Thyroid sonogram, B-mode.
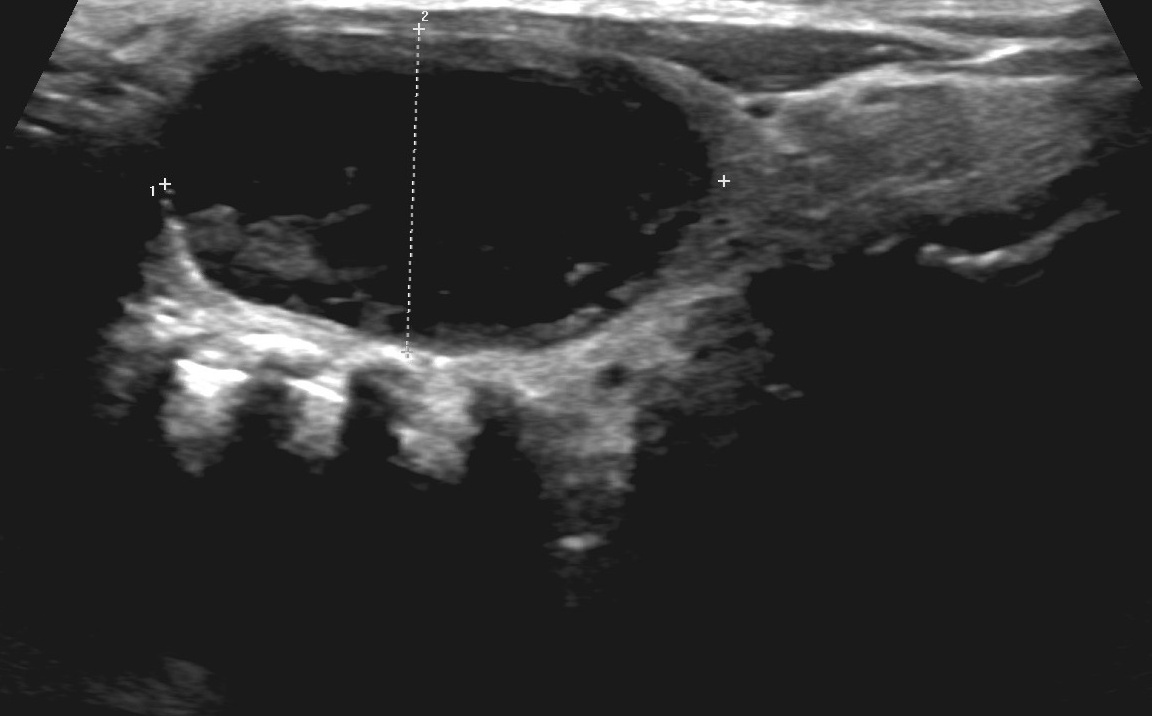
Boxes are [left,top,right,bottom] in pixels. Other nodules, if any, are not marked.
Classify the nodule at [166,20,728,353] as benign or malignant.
Benign.